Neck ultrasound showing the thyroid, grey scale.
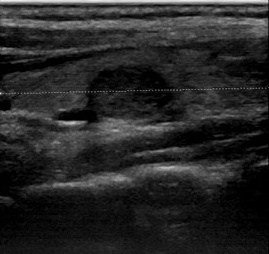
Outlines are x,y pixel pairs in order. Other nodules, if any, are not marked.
Finding: The nodule is at [188,109,182,99,174,98,177,91,168,77,152,68,131,64,100,70,84,91,89,99,85,107,53,112,51,119,56,123,77,122,84,126,114,121,146,126,181,122].
Biopsy outcome: malignant.